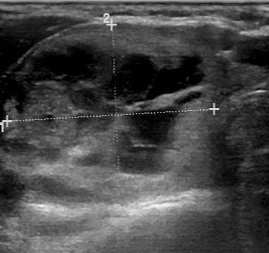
B-mode thyroid ultrasound.
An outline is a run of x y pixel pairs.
Benign nodule (needle biopsy): 26 48 0 82 0 145 11 157 85 189 122 194 167 180 195 158 215 122 211 56 203 40 184 31 90 25.